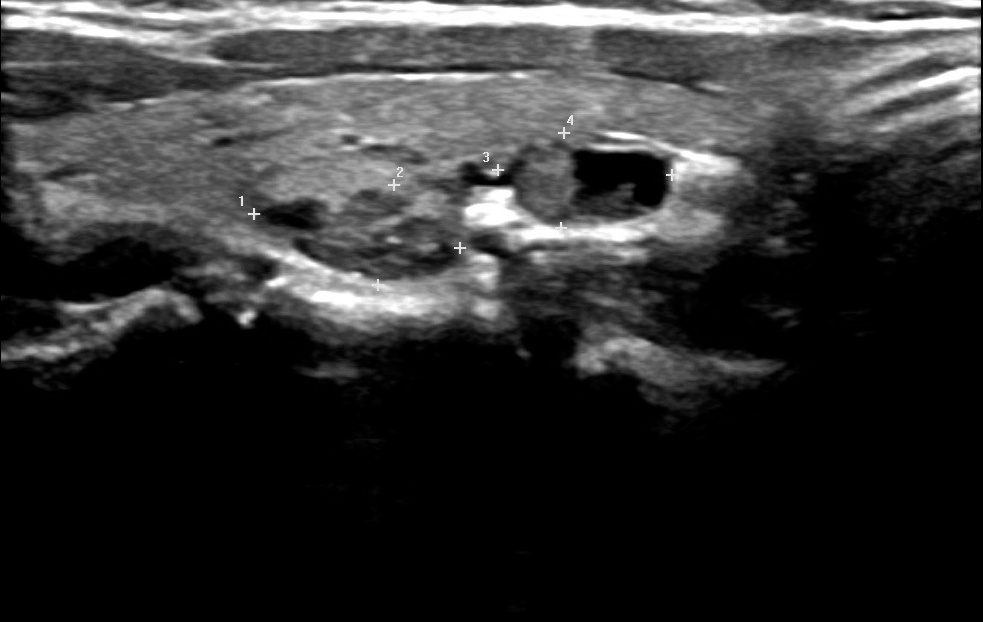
Thyroid sonogram, B-mode.
Calipers are visible.
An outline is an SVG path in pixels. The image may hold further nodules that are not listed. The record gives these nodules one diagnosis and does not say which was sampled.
Two nodules are marked, from left to right: M253 180L249 208L270 235L297 253L362 281L416 284L458 263L473 239L457 201L416 168L390 160L311 156Z; M492 154L498 181L521 205L548 221L575 228L628 227L654 218L680 196V175L664 154L642 143L586 133H534L511 139Z. The diagnosis recorded for this image is benign.